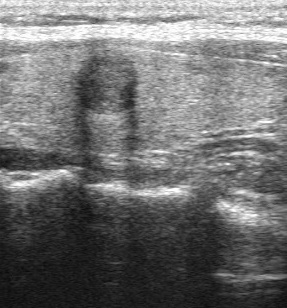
Thyroid sonogram, B-mode.
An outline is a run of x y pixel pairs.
The nodule is at 116 48 94 50 77 62 73 72 72 87 73 93 80 103 91 108 109 111 128 107 135 102 141 90 137 69 130 59. Its width is about a quarter of the image's. It was malignant on biopsy.